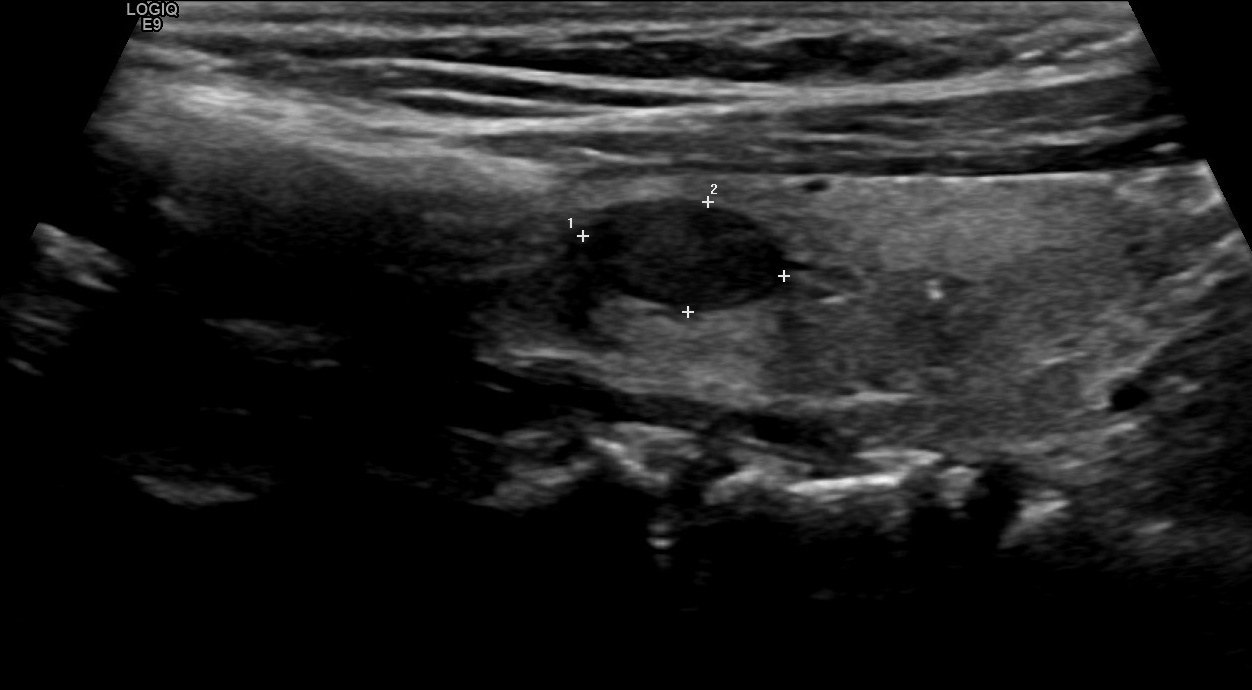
Still image from a thyroid ultrasound examination.
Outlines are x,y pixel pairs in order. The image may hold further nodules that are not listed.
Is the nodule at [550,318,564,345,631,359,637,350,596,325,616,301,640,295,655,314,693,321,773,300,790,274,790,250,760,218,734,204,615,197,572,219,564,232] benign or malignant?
Benign.